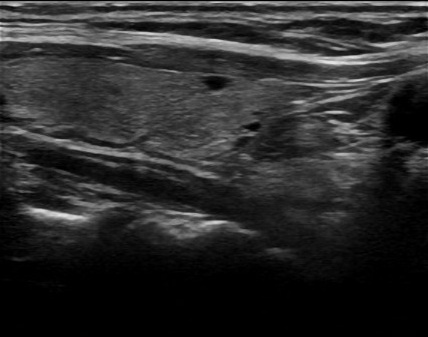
B-mode thyroid ultrasound.
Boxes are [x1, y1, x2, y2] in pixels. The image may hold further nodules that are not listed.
{"nodules": [{"box": [199, 73, 232, 90]}], "recorded_diagnosis": "benign"}